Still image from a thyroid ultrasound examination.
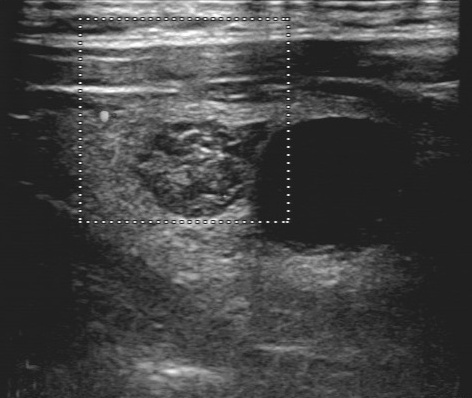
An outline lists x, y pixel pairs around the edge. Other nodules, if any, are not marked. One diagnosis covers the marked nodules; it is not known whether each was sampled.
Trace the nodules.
Two nodules are marked, from left to right: [265, 143, 247, 123, 218, 118, 180, 121, 157, 127, 134, 143, 134, 185, 165, 211, 212, 207, 257, 176]; [278, 125, 266, 155, 257, 210, 268, 226, 286, 240, 317, 247, 357, 247, 387, 236, 410, 217, 416, 182, 410, 137, 360, 117, 315, 111].
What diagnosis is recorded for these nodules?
One diagnosis is recorded for this image: benign.